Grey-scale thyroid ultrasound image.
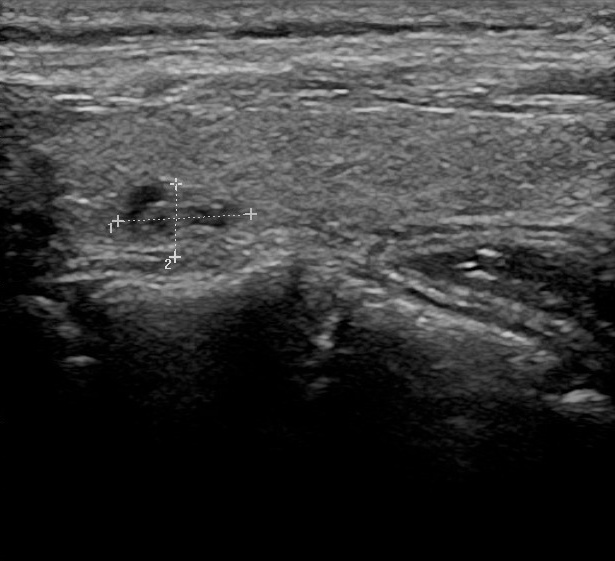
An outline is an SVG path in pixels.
nodule: M109 228L131 251L163 262L193 266L216 251L249 215L234 203L201 186L172 180L144 169L123 193L122 209Z
biopsy: benign